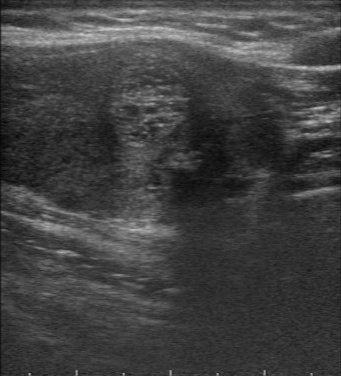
Still image from a thyroid ultrasound examination.
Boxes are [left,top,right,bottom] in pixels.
Malignant nodule (needle biopsy): [109,58,205,171].